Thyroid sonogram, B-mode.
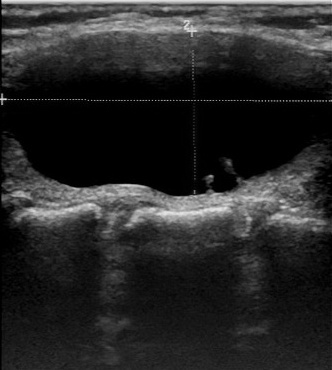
Calipers have been placed.
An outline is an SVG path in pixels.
nodule: M0 60V142L27 175L64 188L136 187L187 200L228 196L332 140V52L272 34L128 27L49 39Z
biopsy: benign